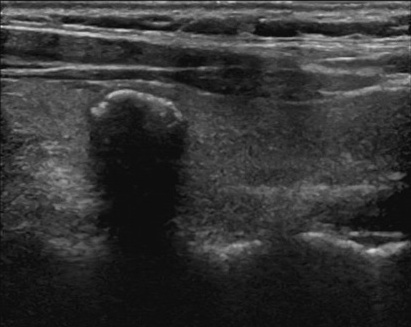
Grey-scale thyroid ultrasound image.
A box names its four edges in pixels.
A focal thyroid nodule is seen at left=87, top=87, right=188, bottom=148. Cytology from needle biopsy was benign.